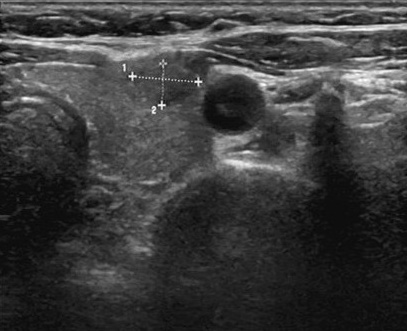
B-mode thyroid ultrasound.
Calipers are visible.
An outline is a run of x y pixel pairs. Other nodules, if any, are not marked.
A focal thyroid nodule is seen at 129 73 128 80 136 89 141 98 150 108 165 109 177 106 197 95 200 86 197 78 194 75 173 65 150 64. It was benign on biopsy.